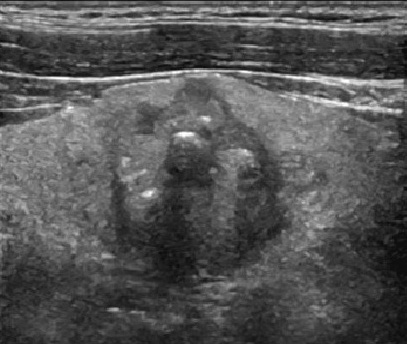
Grey-scale thyroid ultrasound image.
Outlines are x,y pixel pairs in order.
Findings: The nodule is at [133,107,108,133,107,203,126,235,163,261,198,270,253,266,281,241,289,213,279,164,265,143,237,120,222,91,209,79,189,79,162,102].
Cytology: malignant.